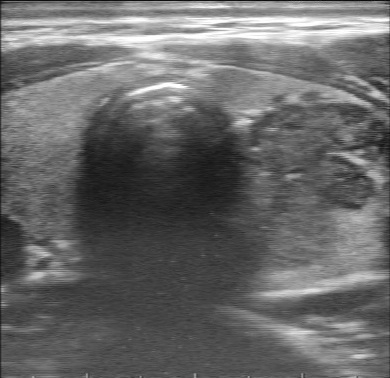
B-mode thyroid ultrasound.
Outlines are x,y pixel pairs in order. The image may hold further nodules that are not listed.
Nodule: [274,93,245,128,236,146,237,158,264,187,271,214,308,207,340,211,367,209,381,193,383,168,390,154,390,129,379,113,361,102,316,92]
Biopsy result: malignant